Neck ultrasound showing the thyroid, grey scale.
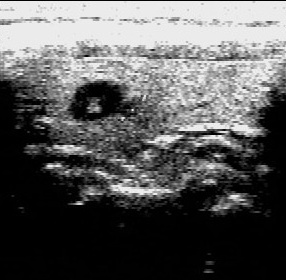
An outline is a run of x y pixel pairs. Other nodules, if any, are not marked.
Malignant nodule (needle biopsy): 66 108 73 121 81 124 101 122 116 115 129 122 138 115 142 100 136 93 132 100 128 100 127 96 129 89 120 81 111 82 98 79 75 87 73 95.